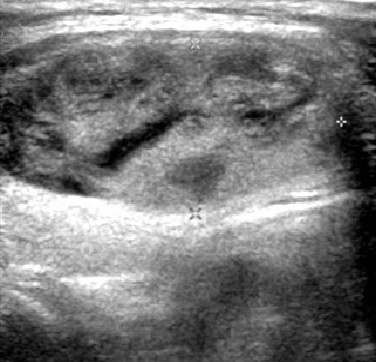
B-mode thyroid ultrasound.
Calipers are visible.
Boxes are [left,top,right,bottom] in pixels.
There is a thyroid nodule at [0,39,343,213]. Biopsy result: benign.